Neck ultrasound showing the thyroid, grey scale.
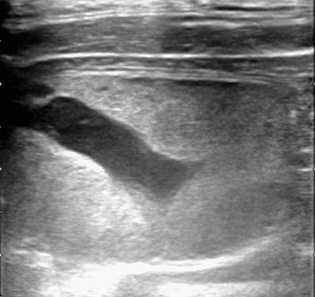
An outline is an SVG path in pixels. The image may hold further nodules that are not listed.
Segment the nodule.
M12 104L9 224L16 242L37 257L191 262L232 256L264 241L299 190L300 119L290 94L268 79L180 68H43L22 83Z
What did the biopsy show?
Benign.